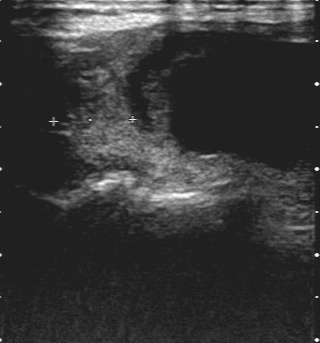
Still image from a thyroid ultrasound examination.
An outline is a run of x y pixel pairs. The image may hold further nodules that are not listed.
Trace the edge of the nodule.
136 70 123 92 137 123 195 152 238 156 280 167 295 156 303 140 306 115 300 68 293 44 277 31 266 27 203 29 170 39
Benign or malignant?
Benign.